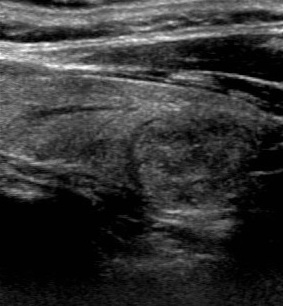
Neck ultrasound showing the thyroid, grey scale.
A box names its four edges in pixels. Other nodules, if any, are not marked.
Benign nodule (needle biopsy): left=132, top=116, right=261, bottom=220.